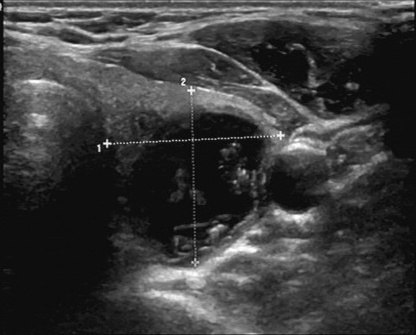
Grey-scale thyroid ultrasound image.
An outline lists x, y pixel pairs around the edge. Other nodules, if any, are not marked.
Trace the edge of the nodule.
[166, 100, 124, 114, 107, 133, 118, 213, 127, 230, 149, 252, 196, 266, 227, 247, 255, 215, 263, 192, 269, 143, 264, 125, 232, 105, 202, 99]
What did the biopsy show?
Benign on needle biopsy.